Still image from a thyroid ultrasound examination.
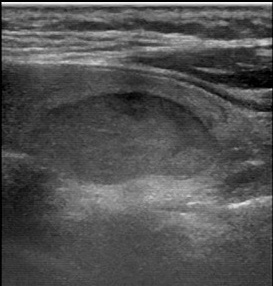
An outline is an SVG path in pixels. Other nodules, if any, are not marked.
The nodule is at M19 142L25 160L49 178L94 190L134 177L194 181L225 154L221 133L203 115L173 98L134 89L84 93L53 101L27 119Z. Benign on needle biopsy.